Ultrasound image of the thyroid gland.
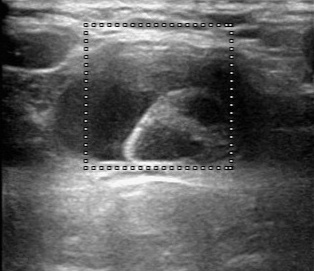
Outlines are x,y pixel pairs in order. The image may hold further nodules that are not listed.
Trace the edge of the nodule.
[49,119,63,149,92,159,234,163,247,149,252,90,240,64,177,51,113,56,66,87]
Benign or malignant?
Benign.